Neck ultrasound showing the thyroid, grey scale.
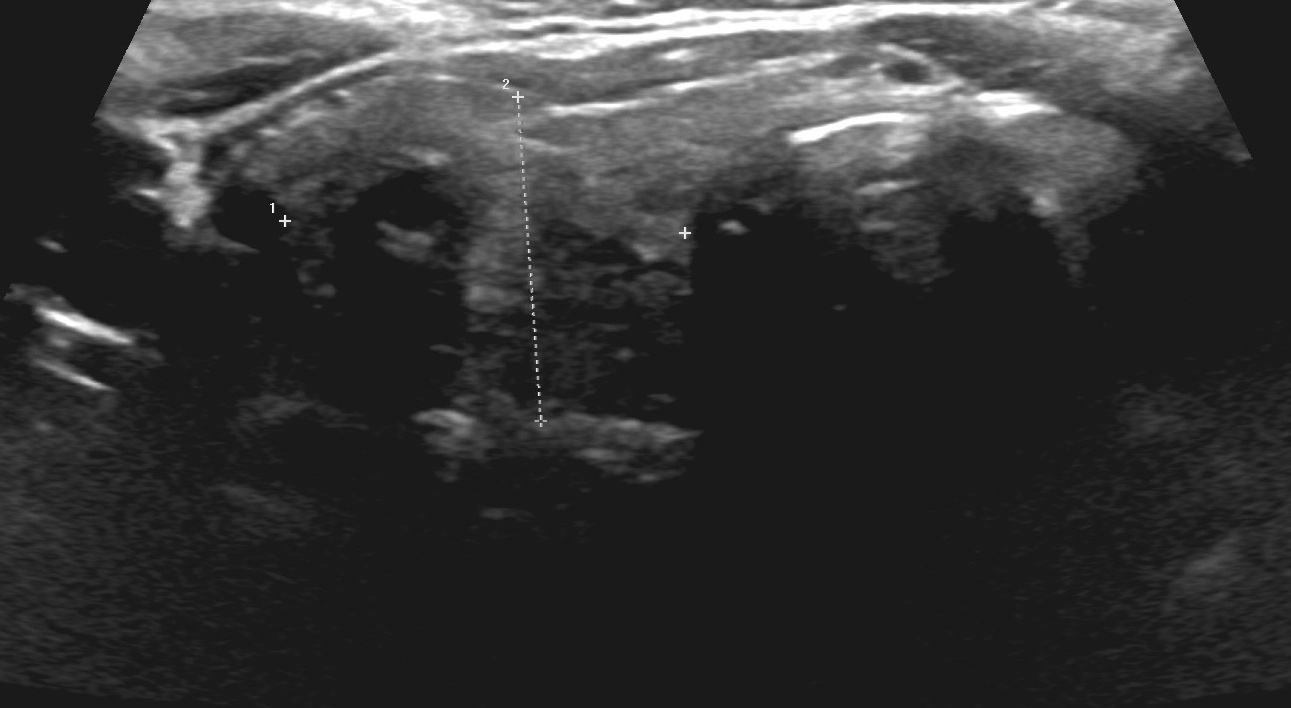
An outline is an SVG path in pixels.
The nodule is at M283 200L281 249L298 293L387 388L443 414L587 421L665 367L694 276L677 220L612 163L561 140L443 133L324 165Z. It was benign on biopsy.